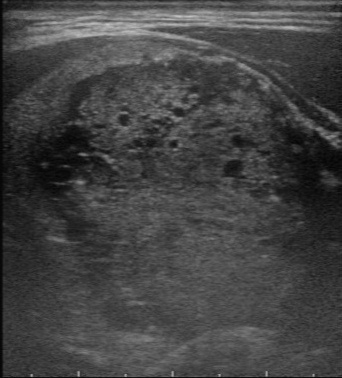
Grey-scale thyroid ultrasound image.
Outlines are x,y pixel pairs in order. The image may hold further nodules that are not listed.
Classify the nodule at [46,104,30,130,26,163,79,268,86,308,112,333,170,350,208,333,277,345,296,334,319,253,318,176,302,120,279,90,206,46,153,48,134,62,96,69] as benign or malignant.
Malignant.